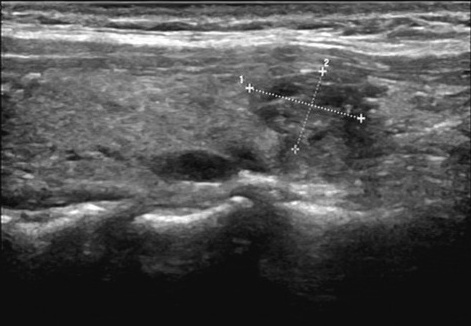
B-mode ultrasound of the thyroid.
Calipers have been placed.
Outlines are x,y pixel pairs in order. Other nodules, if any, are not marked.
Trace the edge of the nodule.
[247,88,247,105,254,119,290,148,308,151,348,144,362,133,365,126,365,101,360,90,351,79,334,69,312,65,284,66,260,75]
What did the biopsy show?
Benign.